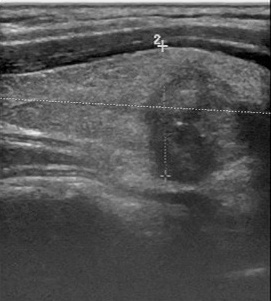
B-mode ultrasound of the thyroid.
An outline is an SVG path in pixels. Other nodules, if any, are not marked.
Malignant nodule (needle biopsy): M185 60L142 101L137 114L148 136L151 179L191 186L212 181L216 175L264 151L271 142V111L264 104L245 102L234 84L220 79L202 62Z. It spans about half of the image width.